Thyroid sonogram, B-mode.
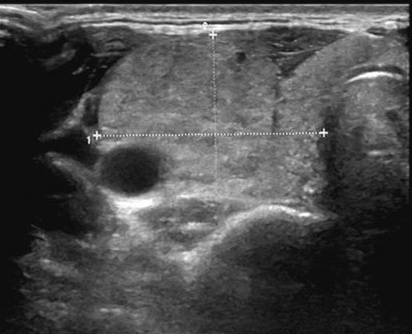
The image carries calipers.
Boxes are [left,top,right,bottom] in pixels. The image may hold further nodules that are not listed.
Location: [96,37,274,182]
Cytology: benign